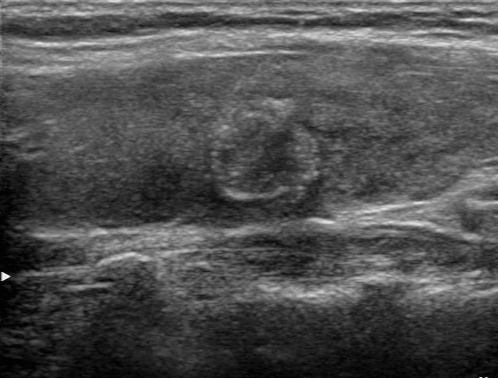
Neck ultrasound showing the thyroid, grey scale.
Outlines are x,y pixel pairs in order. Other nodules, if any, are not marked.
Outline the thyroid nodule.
[242,84,227,94,200,126,202,184,212,200,233,210,277,223,298,218,314,203,328,181,332,149,327,138,313,127,291,89,254,82]
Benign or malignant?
Malignant.